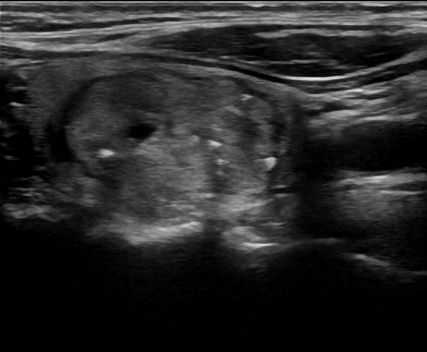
B-mode thyroid ultrasound.
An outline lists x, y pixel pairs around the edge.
Finding: A nodule is marked at [64, 100, 60, 122, 80, 169, 115, 195, 150, 206, 218, 204, 254, 197, 273, 185, 287, 154, 285, 127, 277, 110, 230, 83, 141, 68, 83, 82].
Biopsy outcome: malignant.